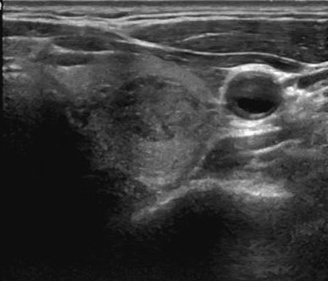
Thyroid sonogram, B-mode.
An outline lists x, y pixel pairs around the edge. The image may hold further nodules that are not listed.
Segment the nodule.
[84, 92, 89, 104, 100, 109, 134, 140, 177, 143, 196, 136, 216, 116, 215, 104, 203, 99, 185, 82, 153, 73, 132, 78, 116, 87, 110, 82, 87, 82]
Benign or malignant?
Benign.